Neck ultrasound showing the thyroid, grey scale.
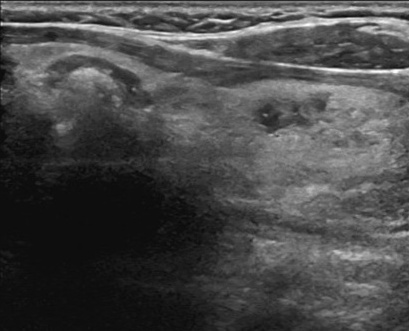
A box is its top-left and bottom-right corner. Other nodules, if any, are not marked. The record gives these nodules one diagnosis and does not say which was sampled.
Two nodules are marked, from left to right: (46, 59), (137, 126); (254, 102), (367, 150). One diagnosis is recorded for this image: benign.